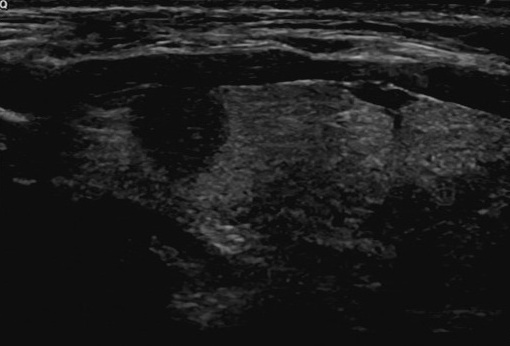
B-mode ultrasound of the thyroid.
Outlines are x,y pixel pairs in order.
Ultrasound: There is a thyroid nodule at [123,96,118,107,118,122,123,133,161,170,172,174,199,172,209,166,220,153,225,142,226,123,219,86,206,82,146,82]. Its width is about a fifth of the image's.
Biopsy: malignant.